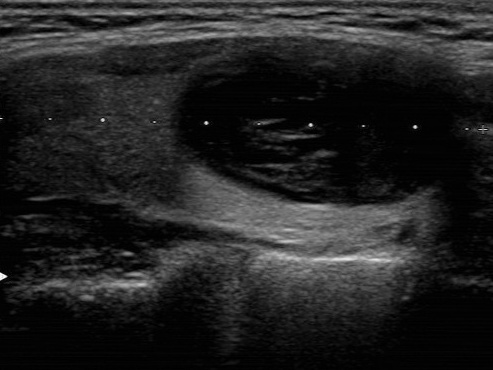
Grey-scale thyroid ultrasound image.
Calipers are visible.
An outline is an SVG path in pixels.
A focal thyroid nodule is seen at M173 93L170 120L185 156L260 192L311 206L372 208L408 198L455 174L473 151V111L464 87L410 48L250 39L206 52Z. It spans about three fifths of the image width. Cytology from needle biopsy was benign.